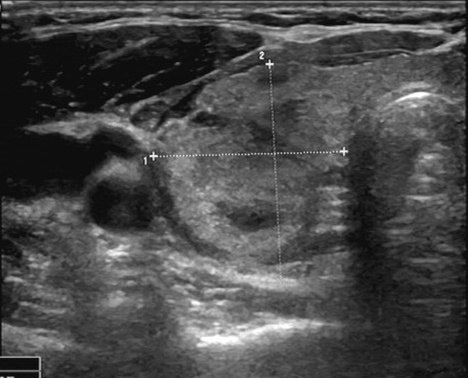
B-mode ultrasound of the thyroid.
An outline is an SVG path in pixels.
nodule: M251 65L209 81L178 103L155 129L149 147L171 223L193 253L234 275L286 283L311 273L339 244L350 154L343 118L321 85L294 67Z
biopsy: benign